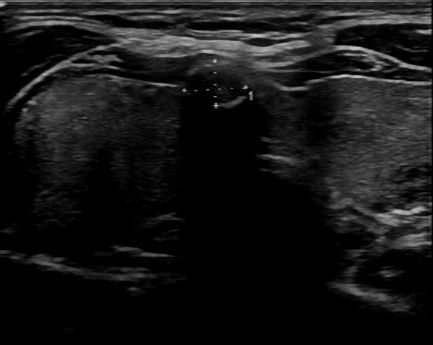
Still image from a thyroid ultrasound examination.
Calipers are visible.
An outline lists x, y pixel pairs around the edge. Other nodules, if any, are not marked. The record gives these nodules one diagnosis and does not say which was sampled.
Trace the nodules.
There are two marked nodules (left to right): [176, 82, 180, 96, 203, 108, 220, 107, 235, 103, 243, 98, 248, 88, 247, 78, 241, 69, 209, 56, 187, 66, 180, 74]; [431, 159, 418, 160, 408, 163, 395, 163, 387, 168, 378, 170, 373, 179, 375, 189, 389, 200, 395, 202, 419, 202, 424, 200, 431, 201].
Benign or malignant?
The diagnosis recorded for this image is malignant.